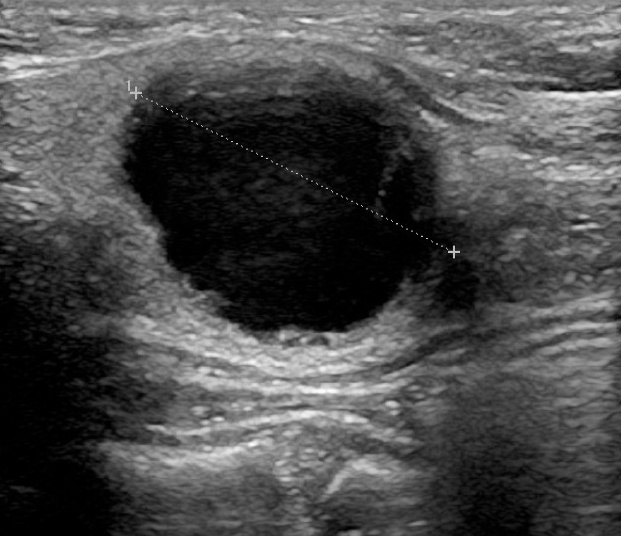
Thyroid sonogram, B-mode.
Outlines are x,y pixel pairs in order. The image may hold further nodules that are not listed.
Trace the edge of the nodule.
[128,94,107,137,108,174,141,250,174,290,223,323,297,342,368,337,428,302,459,238,456,186,424,120,391,96,334,69,248,66,182,69]
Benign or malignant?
Benign.